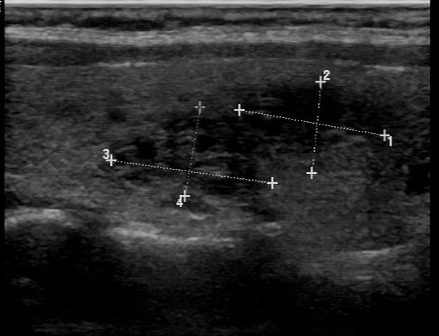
Neck ultrasound showing the thyroid, grey scale.
Calipers have been placed.
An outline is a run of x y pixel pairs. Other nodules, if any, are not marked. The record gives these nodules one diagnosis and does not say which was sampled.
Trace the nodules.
Two nodules are marked, from left to right: 109 139 100 160 108 179 129 200 147 210 195 220 240 222 255 219 266 207 267 186 252 150 232 121 215 109 195 103 166 105 124 122; 232 95 232 113 245 139 265 159 288 173 312 177 376 175 396 164 407 142 403 118 394 106 366 85 346 78 298 75 258 82.
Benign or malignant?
The diagnosis recorded for this image is benign.